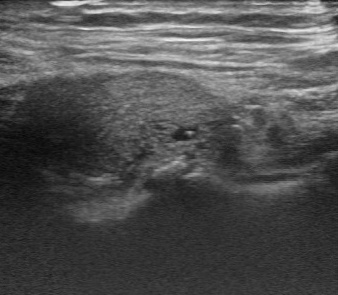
Still image from a thyroid ultrasound examination.
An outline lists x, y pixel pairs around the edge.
Location: [7, 106, 7, 127, 33, 184, 49, 202, 76, 209, 111, 209, 202, 186, 235, 165, 245, 137, 245, 116, 237, 103, 175, 71, 45, 72, 20, 82]
Cytology: benign